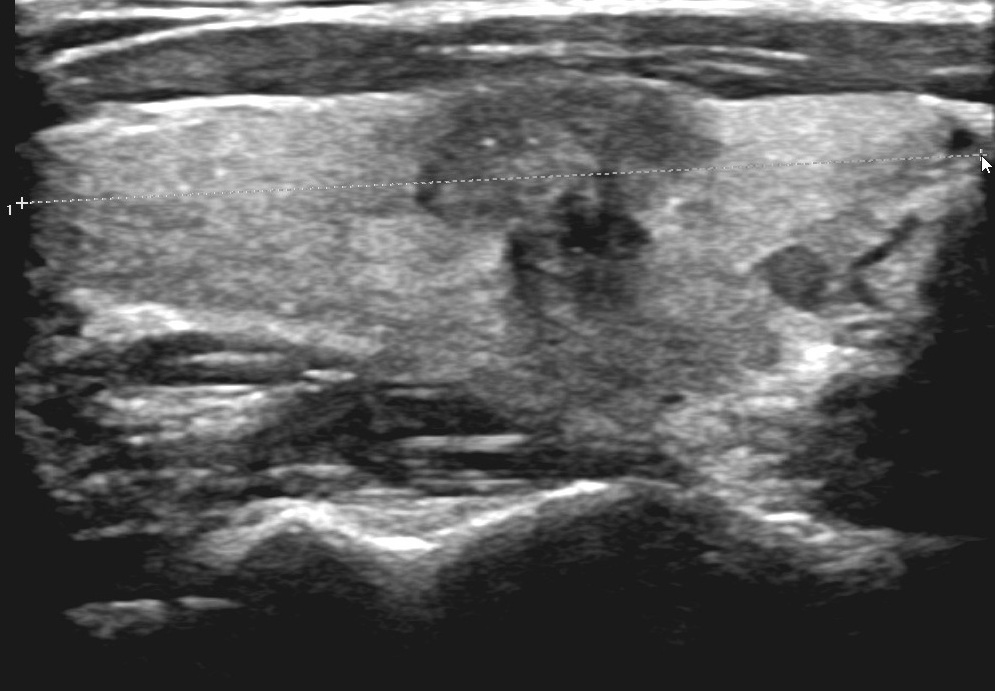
Neck ultrasound showing the thyroid, grey scale.
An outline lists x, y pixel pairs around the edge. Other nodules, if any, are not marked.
{"nodules": [{"outline": [405, 127, 399, 154, 406, 189, 426, 212, 507, 256, 527, 316, 571, 328, 620, 328, 652, 308, 664, 224, 707, 179, 716, 150, 712, 126, 696, 104, 628, 78, 509, 81, 429, 107]}], "biopsy": "malignant"}